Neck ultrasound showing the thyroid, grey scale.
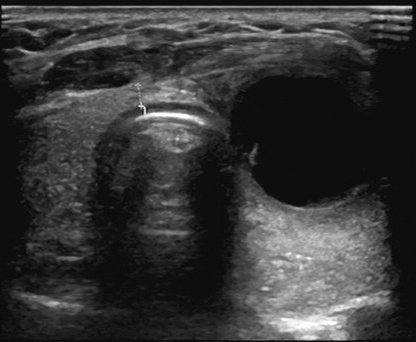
Calipers are visible.
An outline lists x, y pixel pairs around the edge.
Findings: There is a thyroid nodule at [244, 85, 234, 110, 237, 149, 257, 187, 272, 201, 288, 209, 341, 208, 358, 203, 369, 192, 374, 179, 373, 138, 366, 112, 345, 81, 333, 75, 255, 77]. It spans about a third of the image width.
Cytology: benign.